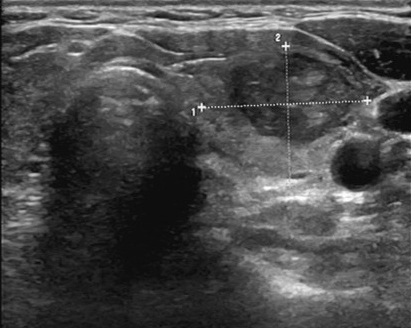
Grey-scale thyroid ultrasound image.
Calipers are visible.
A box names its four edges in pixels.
Biopsy-proven malignant nodule at left=221, top=51, right=365, bottom=142.